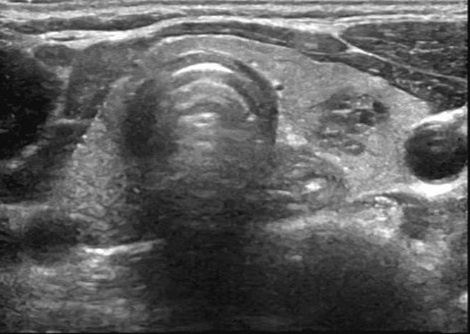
Thyroid sonogram, B-mode.
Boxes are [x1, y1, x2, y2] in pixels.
A focal thyroid nodule is seen at [303, 83, 392, 157]. Its width is about a fifth of the image's. It was benign on biopsy.